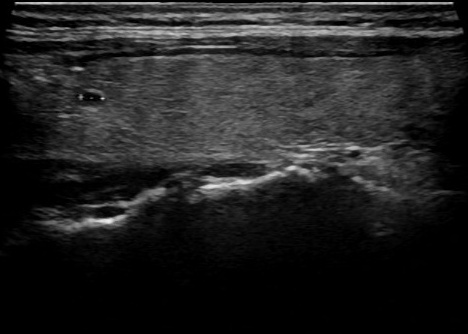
Still image from a thyroid ultrasound examination.
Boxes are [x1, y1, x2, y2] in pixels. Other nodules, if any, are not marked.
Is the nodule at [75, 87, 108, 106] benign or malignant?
Benign.